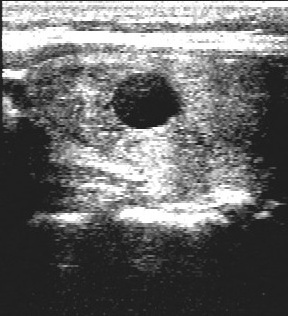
Neck ultrasound showing the thyroid, grey scale.
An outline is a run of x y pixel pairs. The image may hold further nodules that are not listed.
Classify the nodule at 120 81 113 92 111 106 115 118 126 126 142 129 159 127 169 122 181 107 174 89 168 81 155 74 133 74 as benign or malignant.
It was benign on biopsy.